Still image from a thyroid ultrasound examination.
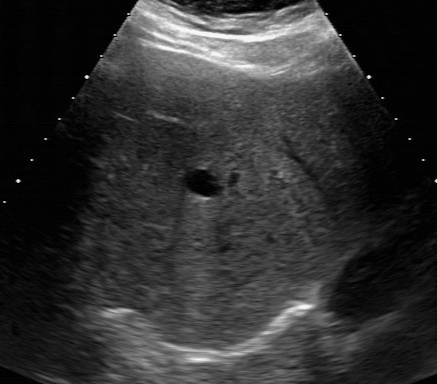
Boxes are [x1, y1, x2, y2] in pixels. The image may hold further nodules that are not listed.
Location: [179, 163, 223, 199]
Diagnosis: benign